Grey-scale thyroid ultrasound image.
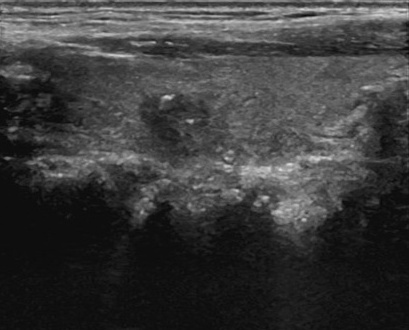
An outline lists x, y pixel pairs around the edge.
Biopsy-proven benign nodule at [148, 96, 140, 107, 140, 115, 143, 120, 144, 132, 148, 138, 156, 144, 177, 153, 188, 153, 196, 148, 202, 140, 208, 122, 208, 109, 202, 99, 198, 96, 183, 92, 153, 92].